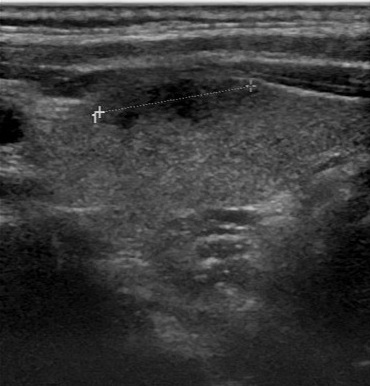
Thyroid sonogram, B-mode.
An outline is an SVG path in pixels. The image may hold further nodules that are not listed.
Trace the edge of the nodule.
M264 89L258 81L211 67L158 71L104 91L94 107L91 121L132 130L194 124L238 112L258 102Z
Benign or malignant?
Benign on needle biopsy.